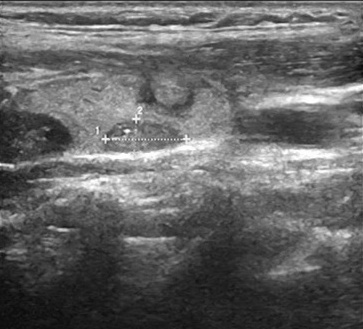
B-mode ultrasound of the thyroid.
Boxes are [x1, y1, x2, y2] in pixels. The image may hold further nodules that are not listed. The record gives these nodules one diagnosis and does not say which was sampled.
{"nodules": [{"box": [0, 107, 71, 164]}, {"box": [105, 118, 184, 152]}, {"box": [144, 70, 192, 112]}], "recorded_diagnosis": "benign"}